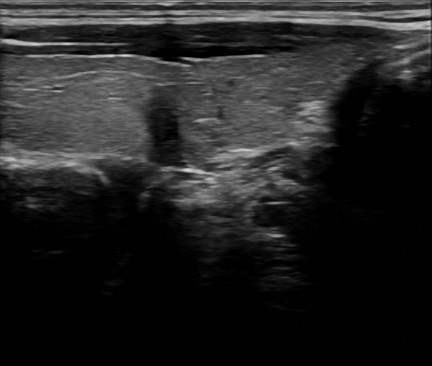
B-mode ultrasound of the thyroid.
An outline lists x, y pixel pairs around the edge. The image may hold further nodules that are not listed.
{"nodules": [{"outline": [149, 101, 142, 110, 142, 143, 146, 155, 157, 167, 176, 169, 187, 165, 190, 154, 187, 146, 185, 126, 177, 105, 163, 98]}], "biopsy": "malignant"}